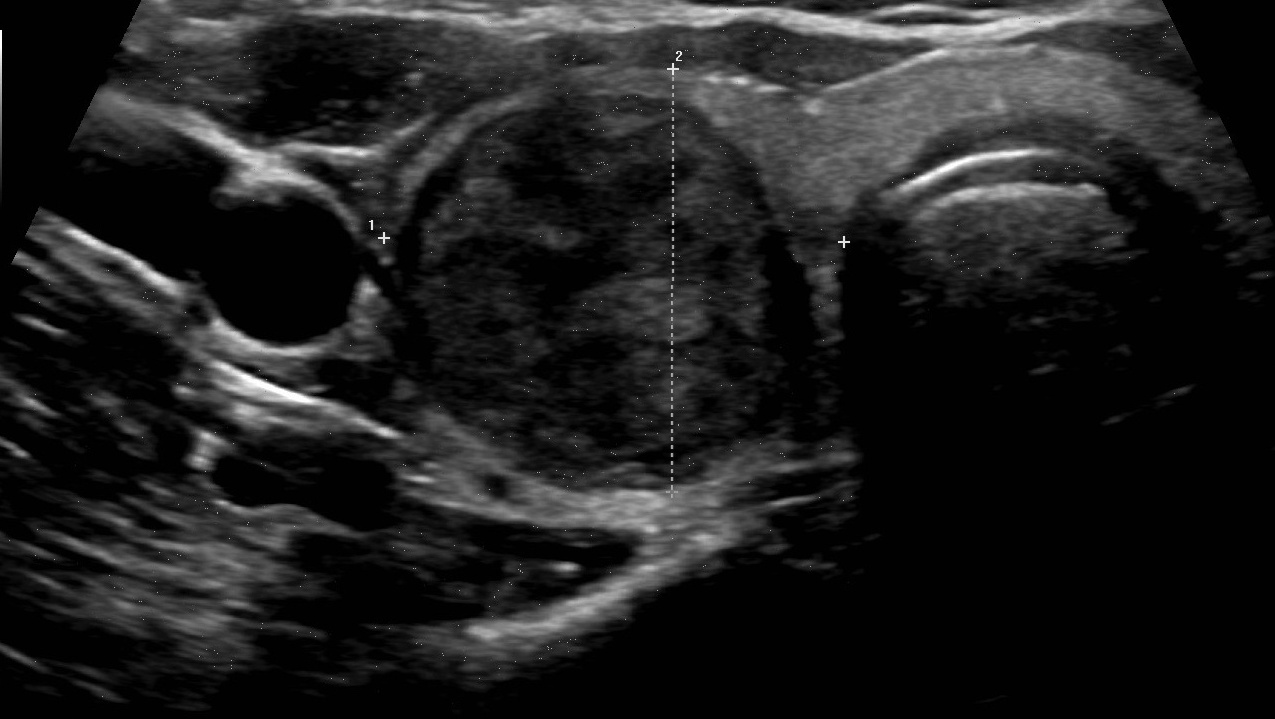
B-mode ultrasound of the thyroid.
Calipers have been placed.
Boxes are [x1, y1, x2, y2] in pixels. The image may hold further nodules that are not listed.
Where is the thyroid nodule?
[386, 95, 826, 496]
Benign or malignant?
Malignant on needle biopsy.